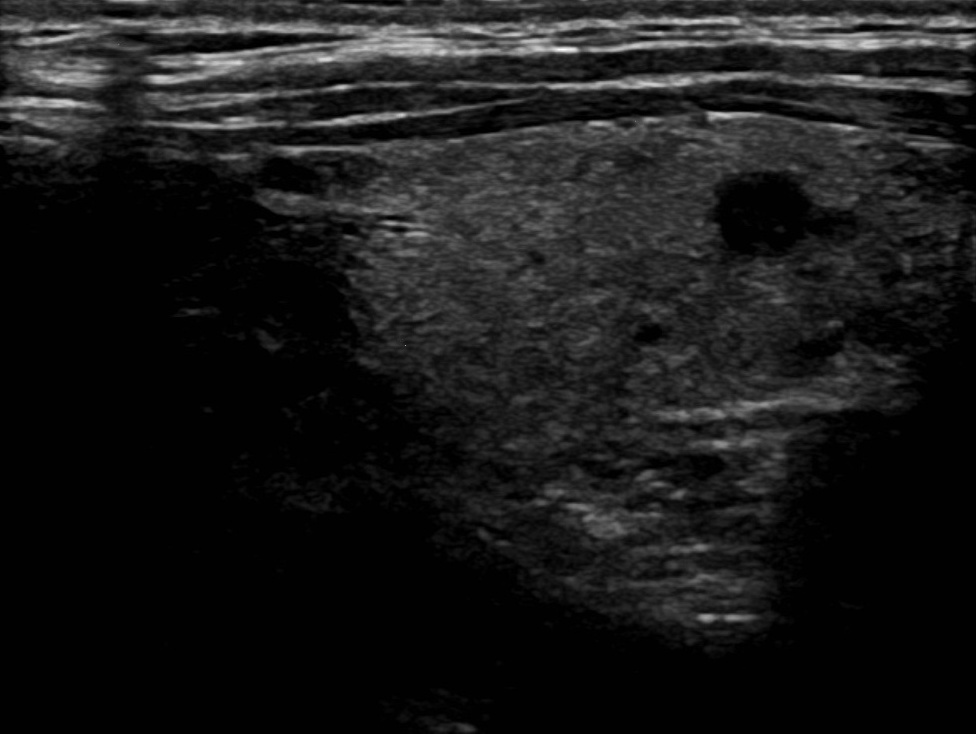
Still image from a thyroid ultrasound examination.
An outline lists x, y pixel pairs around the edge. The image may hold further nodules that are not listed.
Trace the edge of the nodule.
[715, 182, 707, 218, 718, 240, 734, 255, 766, 261, 807, 247, 833, 250, 858, 238, 860, 220, 847, 211, 821, 205, 809, 191, 805, 176, 797, 170, 733, 171]
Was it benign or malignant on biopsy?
Benign on needle biopsy.